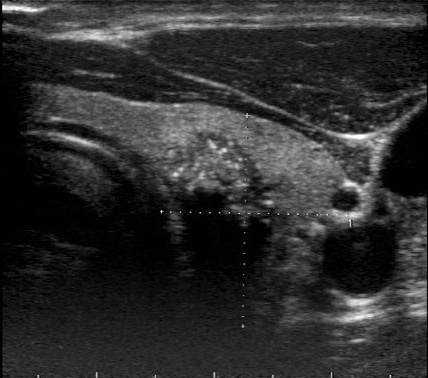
Still image from a thyroid ultrasound examination.
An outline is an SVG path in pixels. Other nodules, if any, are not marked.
Nodule: M166 149L160 157L174 185L184 228L191 240L217 252L243 251L264 243L273 218L272 197L264 170L246 146L227 133L201 131L195 143Z
Biopsy result: malignant